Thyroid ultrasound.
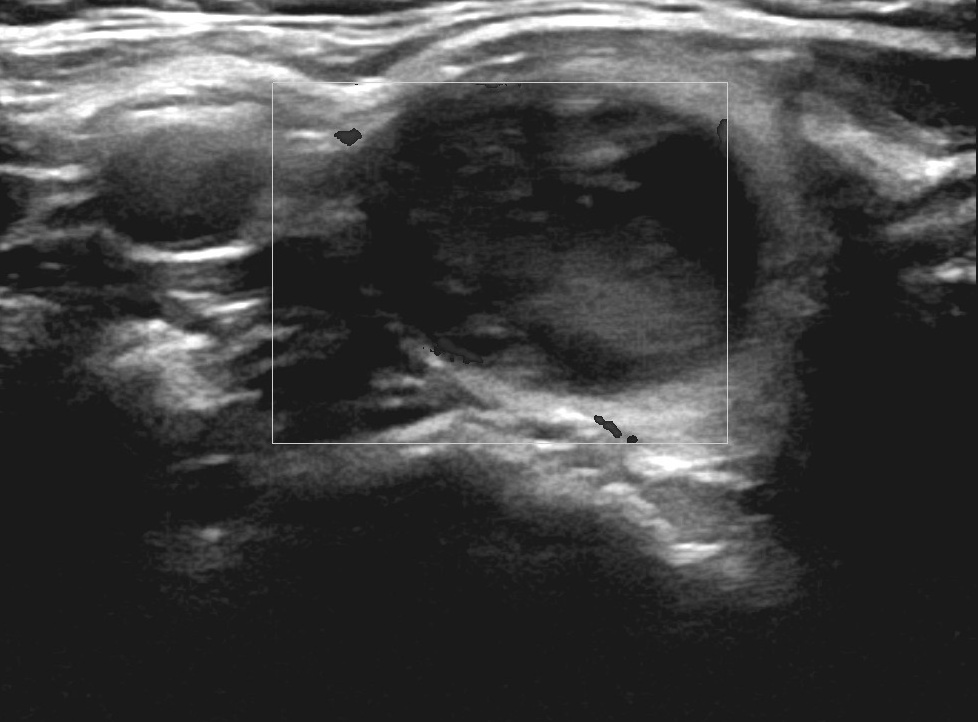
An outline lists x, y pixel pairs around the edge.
Benign nodule (needle biopsy): [384, 123, 355, 171, 359, 267, 395, 321, 435, 353, 549, 394, 626, 392, 740, 330, 763, 242, 755, 193, 735, 157, 662, 103, 590, 76, 509, 78, 430, 93].